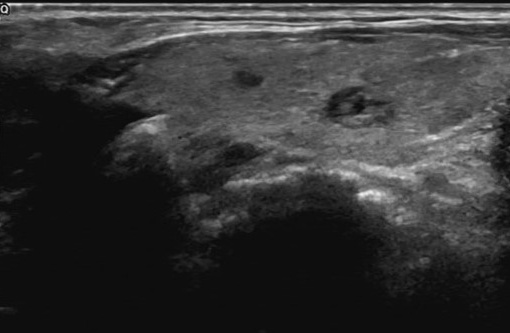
Still image from a thyroid ultrasound examination.
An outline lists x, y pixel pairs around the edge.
Location: [318, 105, 320, 121, 339, 126, 349, 131, 379, 129, 394, 118, 397, 109, 393, 98, 372, 87, 348, 85, 334, 88, 323, 97]
Cytology: benign